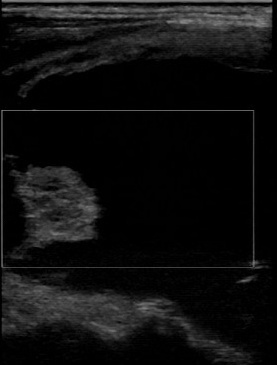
Still image from a thyroid ultrasound examination.
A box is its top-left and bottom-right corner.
Findings: There is a thyroid nodule at (0, 49), (269, 343).
Cytology: benign.